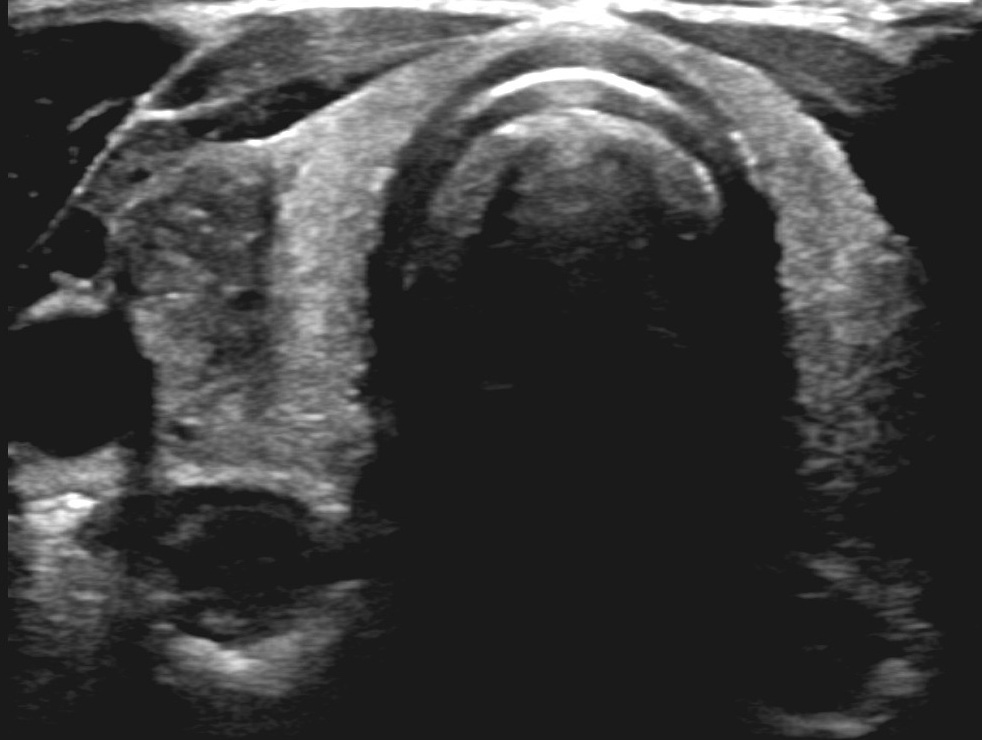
B-mode thyroid ultrasound.
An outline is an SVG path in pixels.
A nodule is marked at M270 149L198 158L165 189L139 199L121 240L126 286L151 351L195 413L217 420L271 418L288 403L285 216L293 169Z. Biopsy result: malignant.